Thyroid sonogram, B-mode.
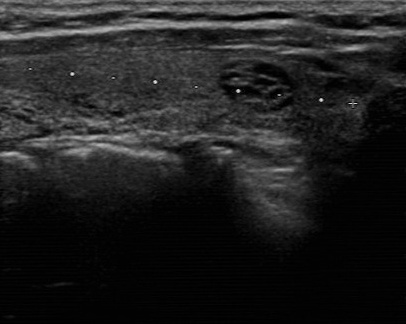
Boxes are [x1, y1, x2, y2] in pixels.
Findings: Thyroid nodule: [216, 57, 298, 121].
Cytology: benign.